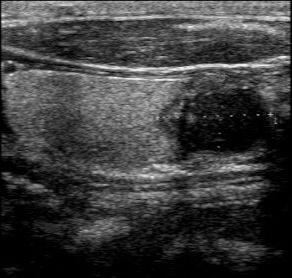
Neck ultrasound showing the thyroid, grey scale.
Calipers have been placed.
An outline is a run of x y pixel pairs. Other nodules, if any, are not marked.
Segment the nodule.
165 102 158 128 166 139 174 161 186 168 219 170 262 160 273 151 278 125 277 112 269 93 247 78 213 71 199 72 184 78
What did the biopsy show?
Cytology from needle biopsy was benign.